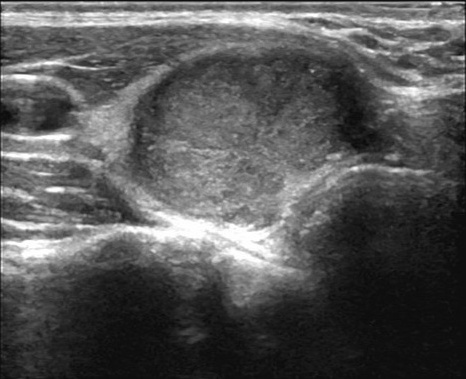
Neck ultrasound showing the thyroid, grey scale.
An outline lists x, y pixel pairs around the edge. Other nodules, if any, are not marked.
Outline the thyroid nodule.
[365, 78, 342, 63, 292, 48, 196, 55, 169, 69, 137, 98, 128, 169, 135, 183, 169, 212, 223, 227, 263, 228, 323, 167, 378, 149]
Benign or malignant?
Benign on needle biopsy.